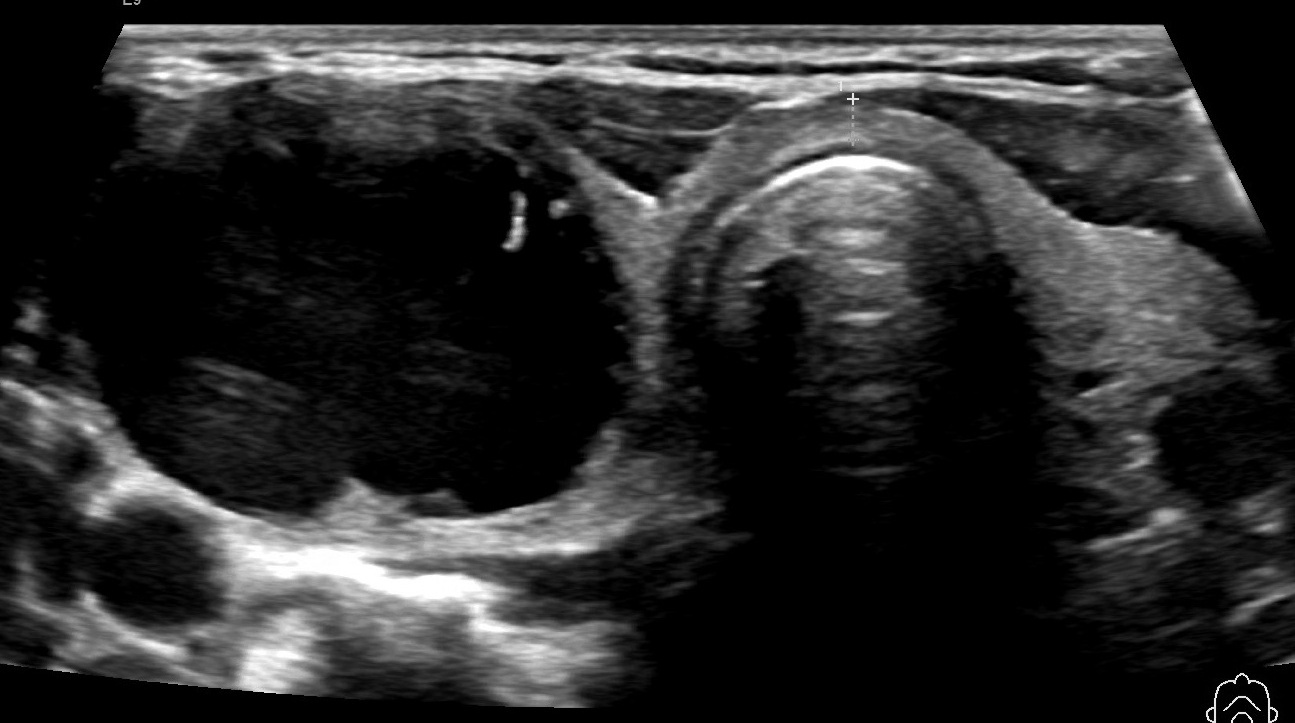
B-mode thyroid ultrasound.
Calipers have been placed.
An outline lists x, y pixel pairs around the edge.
A focal thyroid nodule is seen at [50, 196, 31, 267, 134, 456, 210, 507, 310, 526, 346, 484, 420, 518, 528, 505, 577, 486, 636, 376, 639, 324, 549, 133, 496, 102, 294, 68, 193, 84]. It was benign on biopsy.